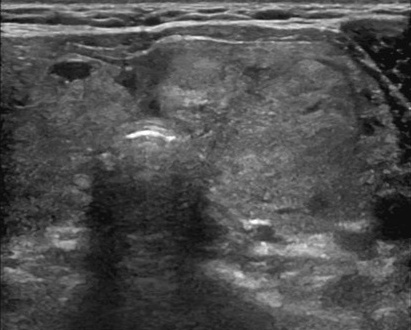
Neck ultrasound showing the thyroid, grey scale.
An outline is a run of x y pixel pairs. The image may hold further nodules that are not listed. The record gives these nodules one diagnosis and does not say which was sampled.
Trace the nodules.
There are two marked nodules (left to right): 89 59 76 59 63 62 49 69 58 85 72 86 90 82 93 80 85 62; 342 59 314 55 271 79 221 118 206 152 215 181 236 194 280 206 307 203 335 190 351 164 360 119 357 88.
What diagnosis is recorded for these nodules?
One diagnosis is recorded for this image: benign.